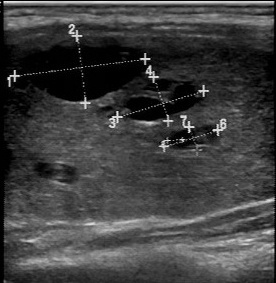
Thyroid sonogram, B-mode.
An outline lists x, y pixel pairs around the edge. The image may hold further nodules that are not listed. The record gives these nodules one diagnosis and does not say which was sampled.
nodule 1: [17, 74, 38, 90, 50, 95, 89, 99, 104, 95, 137, 75, 144, 60, 140, 50, 122, 39, 90, 33, 63, 33, 23, 48, 17, 63]
nodule 2: [195, 85, 183, 78, 169, 75, 145, 79, 133, 84, 111, 106, 109, 117, 118, 122, 153, 123, 183, 118, 194, 106]
nodule 3: [218, 128, 207, 121, 192, 119, 181, 125, 159, 144, 166, 154, 199, 154, 209, 152, 218, 146]
diagnosis: benign (for the image as a whole)